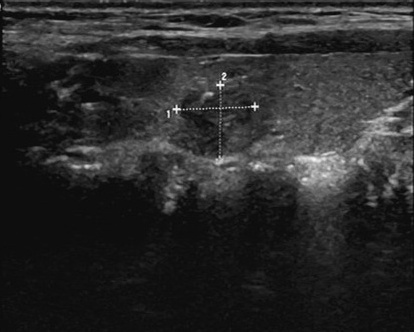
B-mode ultrasound of the thyroid.
Calipers are visible.
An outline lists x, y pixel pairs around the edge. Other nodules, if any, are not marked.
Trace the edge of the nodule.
[244, 68, 220, 70, 216, 77, 187, 90, 177, 105, 179, 117, 165, 133, 164, 142, 208, 165, 219, 166, 239, 162, 252, 146, 269, 137, 279, 121, 278, 95, 274, 87, 249, 76]
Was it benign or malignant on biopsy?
Malignant on needle biopsy.